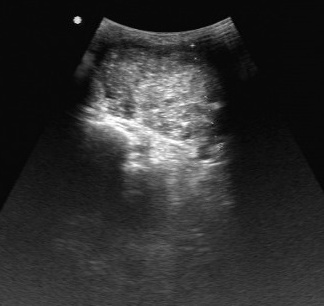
Grey-scale thyroid ultrasound image.
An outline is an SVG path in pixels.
A nodule is marked at M107 54L103 62L102 82L106 94L120 114L161 135L189 143H204L218 138L212 123L222 112V99L212 84L206 67L180 55L153 54L136 49Z. Biopsy result: benign.